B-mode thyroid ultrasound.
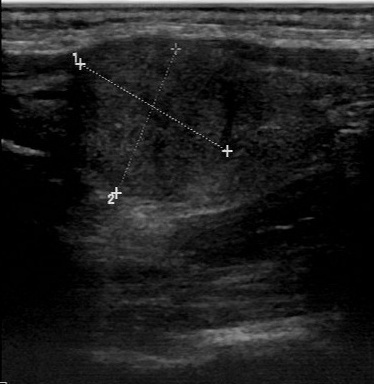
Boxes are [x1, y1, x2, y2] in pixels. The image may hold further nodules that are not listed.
{"nodules": [{"box": [67, 40, 277, 205]}], "biopsy": "malignant"}